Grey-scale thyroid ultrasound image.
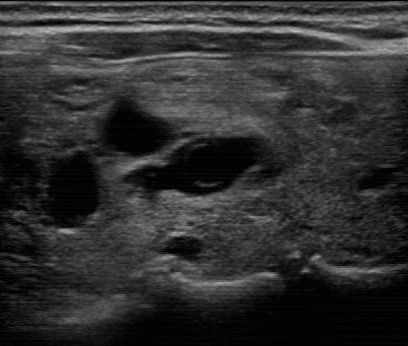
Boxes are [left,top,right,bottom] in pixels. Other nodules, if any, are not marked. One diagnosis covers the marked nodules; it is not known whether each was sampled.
Three nodules are marked, from left to right: [42,154,99,231]; [104,96,170,155]; [126,137,275,192]. One diagnosis is recorded for this image: benign.